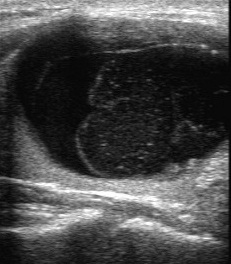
Still image from a thyroid ultrasound examination.
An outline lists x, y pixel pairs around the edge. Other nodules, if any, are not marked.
Nodule: [24, 44, 14, 72, 15, 109, 29, 139, 66, 167, 124, 177, 200, 173, 229, 149, 231, 100, 224, 53, 208, 36, 162, 27, 69, 27]
Biopsy result: benign